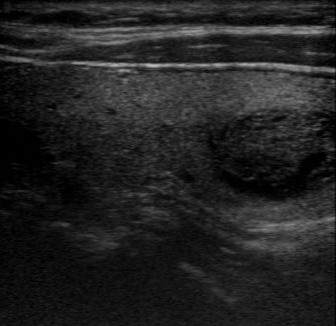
Grey-scale thyroid ultrasound image.
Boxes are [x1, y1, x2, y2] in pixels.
A focal thyroid nodule is seen at [206, 102, 336, 206]. Cytology from needle biopsy was benign.